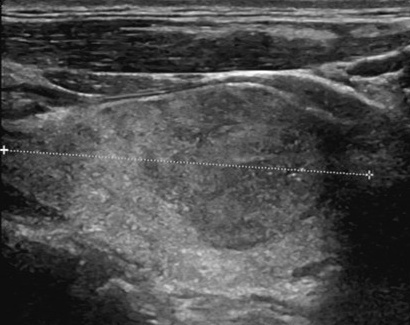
B-mode thyroid ultrasound.
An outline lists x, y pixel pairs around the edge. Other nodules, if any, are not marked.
{"nodules": [{"outline": [316, 131, 292, 122, 249, 121, 211, 131, 190, 144, 178, 158, 172, 187, 193, 230, 214, 245, 248, 249, 283, 233, 306, 216, 323, 198, 331, 178, 328, 148]}], "biopsy": "benign"}